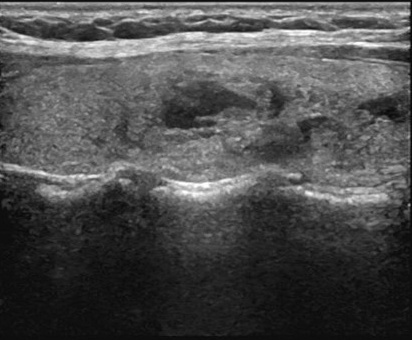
Neck ultrasound showing the thyroid, grey scale.
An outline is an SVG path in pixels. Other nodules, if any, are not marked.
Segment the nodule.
M97 97L102 119L127 153L163 154L205 141L220 147L230 164L275 165L297 187L411 184L412 89L311 86L176 68L104 88Z
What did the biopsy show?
It was benign on biopsy.